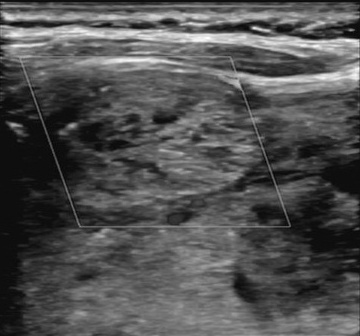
Still image from a thyroid ultrasound examination.
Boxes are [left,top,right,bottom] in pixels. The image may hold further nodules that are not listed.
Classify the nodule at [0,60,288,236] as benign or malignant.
Benign.